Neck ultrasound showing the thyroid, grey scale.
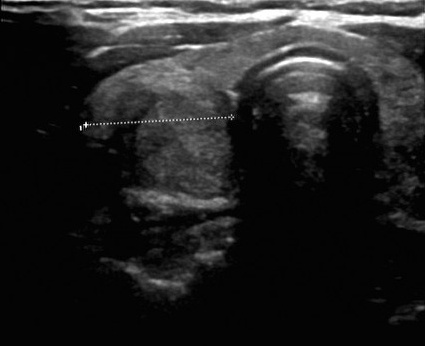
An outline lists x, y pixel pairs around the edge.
nodule: [111, 103, 101, 123, 101, 151, 112, 170, 132, 185, 183, 199, 211, 195, 221, 190, 230, 179, 233, 168, 230, 128, 221, 96, 189, 85, 134, 85]
biopsy: malignant